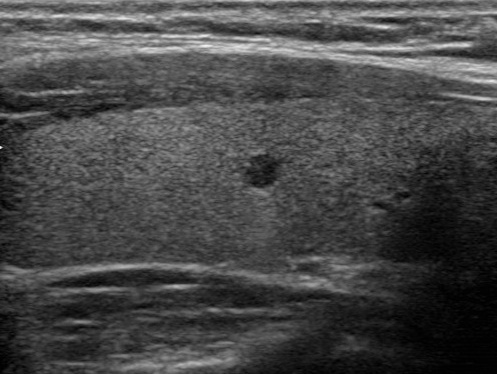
Neck ultrasound showing the thyroid, grey scale.
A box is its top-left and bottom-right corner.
Benign nodule: (240, 149), (280, 190).